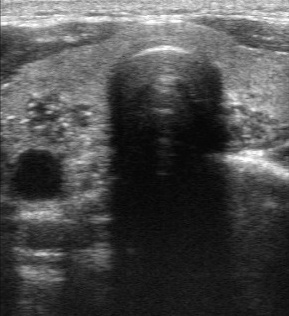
B-mode thyroid ultrasound.
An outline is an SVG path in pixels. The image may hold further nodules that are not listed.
There is a thyroid nodule at M21 118L25 131L42 139L71 145L107 143L110 132L106 120L92 106L83 102H75L70 95L63 92L35 93Z.